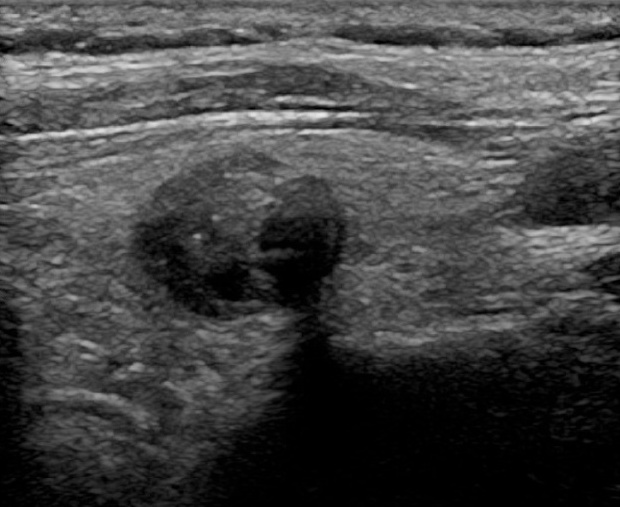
B-mode ultrasound of the thyroid.
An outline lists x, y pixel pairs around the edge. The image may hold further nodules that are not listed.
{"nodules": [{"outline": [141, 192, 124, 221, 124, 259, 137, 281, 171, 308, 211, 322, 308, 316, 335, 292, 351, 240, 353, 204, 314, 167, 242, 142, 200, 144]}], "biopsy": "benign"}